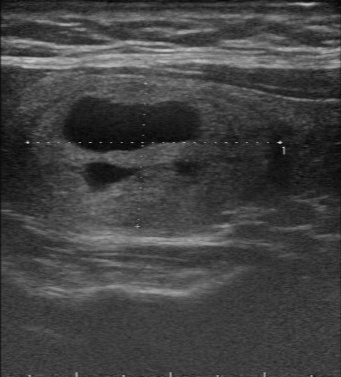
Grey-scale thyroid ultrasound image.
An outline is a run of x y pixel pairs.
Findings: A nodule is marked at 32 111 26 145 51 206 74 223 169 241 211 237 248 206 270 211 291 199 299 148 288 120 254 98 213 83 196 88 112 79 67 90. It spans about three quarters of the image width.
Cytology: malignant.